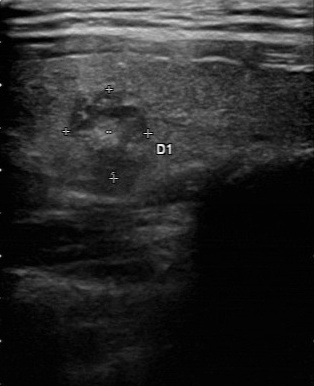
B-mode ultrasound of the thyroid.
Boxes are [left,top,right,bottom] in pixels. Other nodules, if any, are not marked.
Thyroid nodule: [68,75,154,184]. Malignant on needle biopsy.